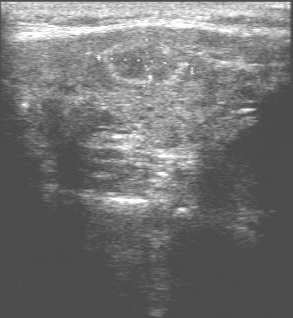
Neck ultrasound showing the thyroid, grey scale.
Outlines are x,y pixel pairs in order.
A focal thyroid nodule is seen at [101,60,110,73,139,86,159,87,181,78,189,62,179,51,144,36,113,44,103,54]. Cytology from needle biopsy was malignant.